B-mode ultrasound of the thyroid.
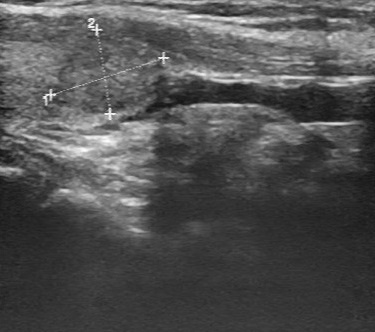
Calipers are visible.
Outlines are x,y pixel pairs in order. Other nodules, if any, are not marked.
Benign nodule (needle biopsy): [44,93,49,101,95,118,139,116,164,93,168,74,167,59,160,49,140,39,86,31,67,47].